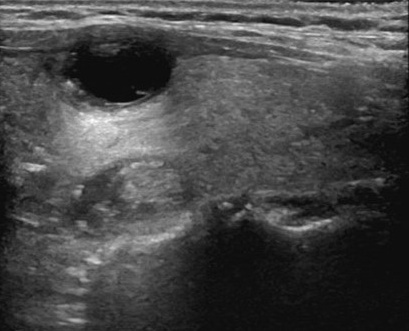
Grey-scale thyroid ultrasound image.
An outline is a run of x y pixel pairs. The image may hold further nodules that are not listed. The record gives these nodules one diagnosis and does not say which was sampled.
Two nodules are marked, from left to right: 44 62 43 74 55 91 86 108 140 107 158 99 167 90 174 65 171 55 160 47 130 44 74 48 48 55; 112 168 115 169 110 177 111 202 113 208 122 213 137 217 166 216 184 207 191 198 192 185 189 174 185 169 161 159 141 159. One diagnosis is recorded for this image: benign.